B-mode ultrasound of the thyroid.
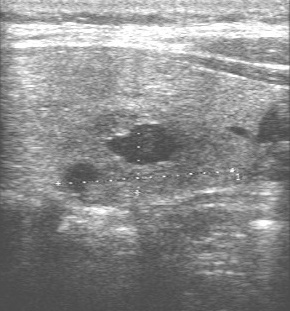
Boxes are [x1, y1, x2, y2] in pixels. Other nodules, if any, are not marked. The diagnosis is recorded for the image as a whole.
{"nodules": [{"box": [53, 110, 210, 198]}], "recorded_diagnosis": "benign"}